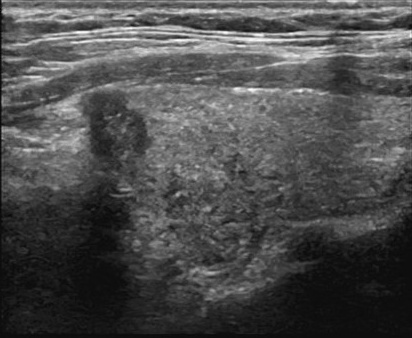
B-mode thyroid ultrasound.
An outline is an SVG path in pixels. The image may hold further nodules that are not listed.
A nodule is marked at M85 92L78 97L74 106L82 114L95 168L100 176L130 175L152 141L146 116L140 108L127 105L131 98L128 90L106 88Z. Biopsy result: malignant.